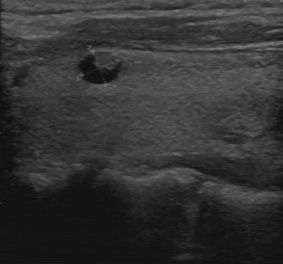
Still image from a thyroid ultrasound examination.
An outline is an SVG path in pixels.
Finding: There is a thyroid nodule at M122 57L115 51H88L84 53L76 63L75 73L82 84L89 86H108L117 80L122 74Z.
Biopsy outcome: benign.